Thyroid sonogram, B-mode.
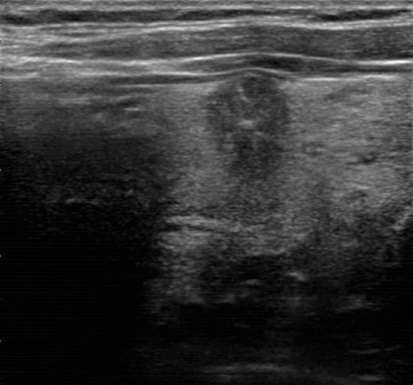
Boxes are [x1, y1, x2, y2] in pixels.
Nodule: [207, 75, 288, 182]
Biopsy result: malignant